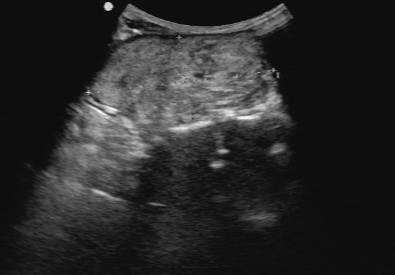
Grey-scale thyroid ultrasound image.
Calipers have been placed.
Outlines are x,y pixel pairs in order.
Benign nodule (needle biopsy): [87,82,93,104,124,127,170,131,253,116,272,87,273,64,267,46,250,33,149,29,112,40,94,58].